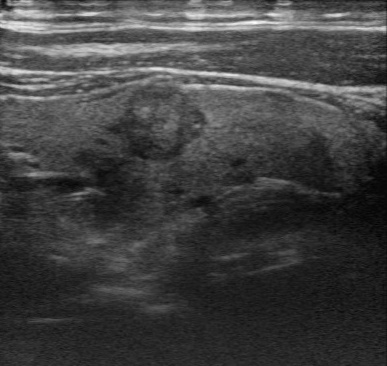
B-mode thyroid ultrasound.
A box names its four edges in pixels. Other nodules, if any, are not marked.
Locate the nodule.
left=106, top=87, right=204, bottom=163
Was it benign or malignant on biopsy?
Needle biopsy: malignant.